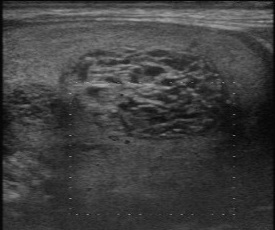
Thyroid ultrasound.
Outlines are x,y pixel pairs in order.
Findings: A nodule is marked at [60,82,72,117,91,130,116,139,189,138,214,122,226,106,226,88,217,67,201,56,181,52,116,49,86,52,65,69].
Cytology: benign.